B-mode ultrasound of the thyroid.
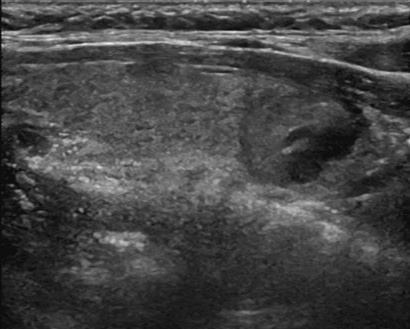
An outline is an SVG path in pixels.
Finding: A nodule is marked at M233 98L230 111L236 122L232 155L239 162L247 183L288 190L293 185L317 181L325 170L347 160L356 163L381 152L383 143L372 131V119L356 102L331 88L288 79L272 85L248 86Z.
Biopsy outcome: malignant.